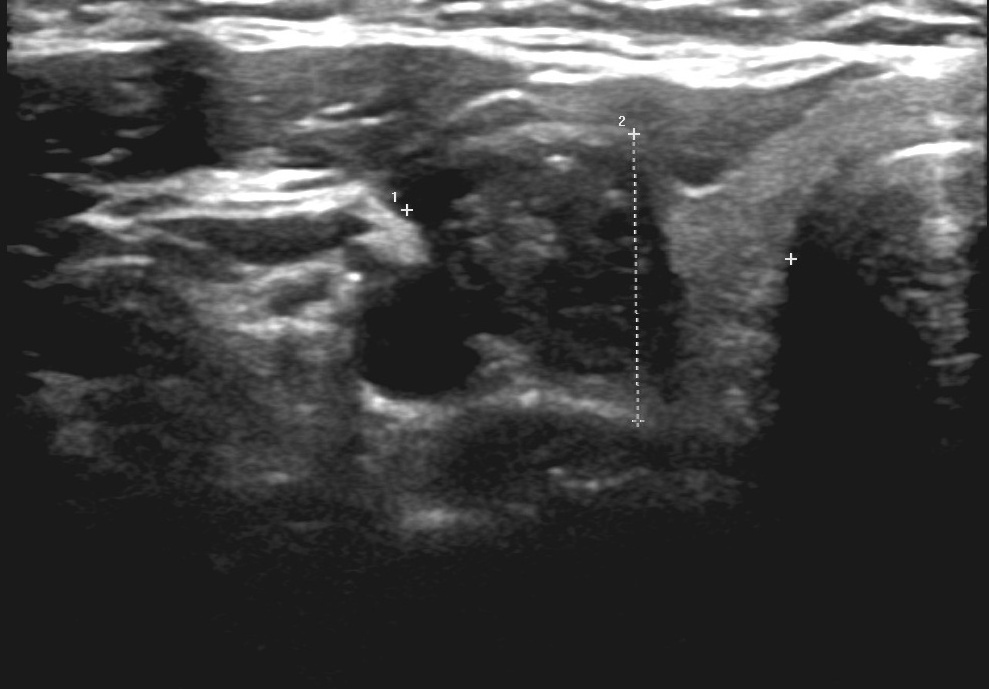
B-mode thyroid ultrasound.
The image carries calipers.
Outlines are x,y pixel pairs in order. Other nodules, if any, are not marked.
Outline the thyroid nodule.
[407,157,398,172,400,201,470,320,509,339,542,378,611,399,664,378,677,363,690,327,688,285,660,180,629,138,512,133,432,144]
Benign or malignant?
Cytology from needle biopsy was benign.